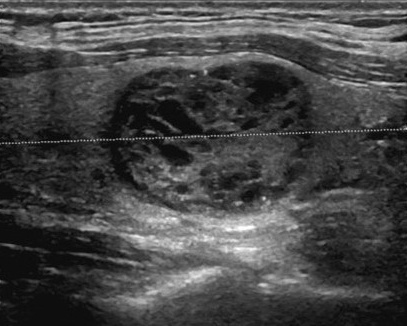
Grey-scale thyroid ultrasound image.
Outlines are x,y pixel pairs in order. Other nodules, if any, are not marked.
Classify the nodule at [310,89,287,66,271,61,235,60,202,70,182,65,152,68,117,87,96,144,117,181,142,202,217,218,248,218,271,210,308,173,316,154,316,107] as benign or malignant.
Benign.